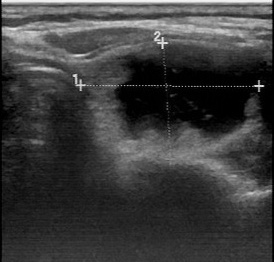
Neck ultrasound showing the thyroid, grey scale.
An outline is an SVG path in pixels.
A focal thyroid nodule is seen at M263 67L255 59L202 55L136 60L125 66L116 79L122 131L132 135L190 132L209 138L233 134L257 92Z. Needle biopsy: benign.